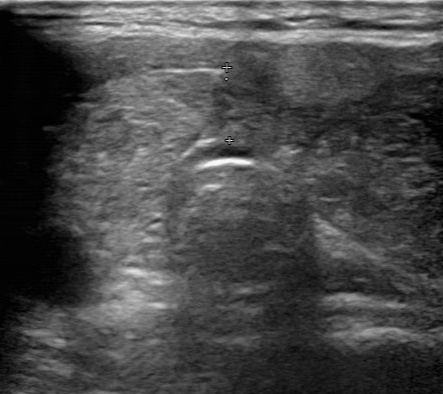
B-mode ultrasound of the thyroid.
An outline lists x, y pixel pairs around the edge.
The nodule is at [180, 87, 188, 105, 205, 120, 215, 133, 226, 139, 237, 141, 260, 139, 280, 114, 280, 103, 273, 96, 267, 95, 257, 88, 225, 74, 201, 73, 188, 76]. Cytology from needle biopsy was benign.